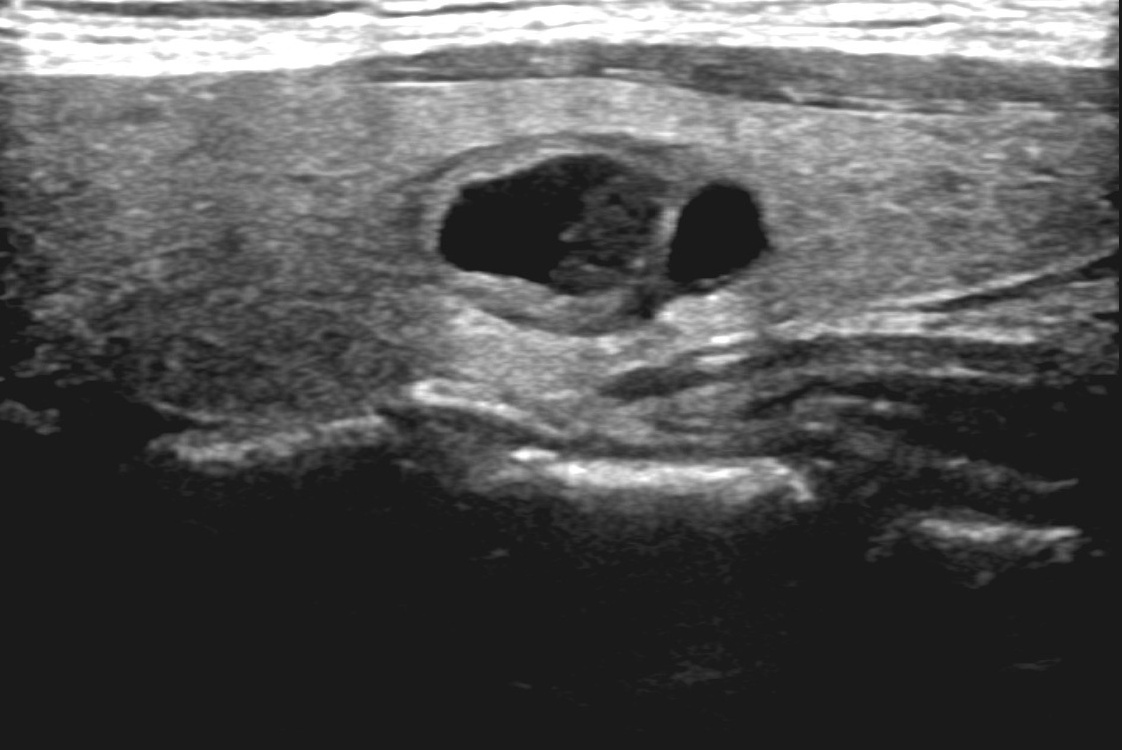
Still image from a thyroid ultrasound examination.
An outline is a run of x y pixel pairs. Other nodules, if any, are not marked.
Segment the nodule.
404 209 404 231 430 269 484 307 563 330 642 323 701 304 779 260 783 232 769 192 745 172 636 130 563 136 464 159 427 176
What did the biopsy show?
Biopsy result: benign.